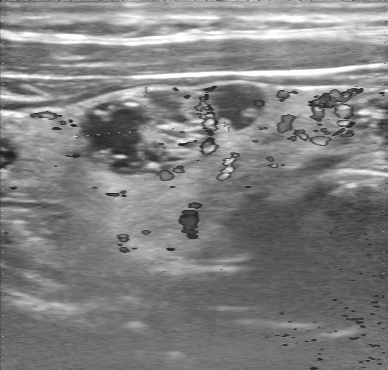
Ultrasound image of the thyroid gland.
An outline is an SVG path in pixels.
The nodule is at M269 96L265 89L243 81L114 92L79 107L65 154L97 171L135 179L161 177L253 133L265 115Z. Needle biopsy: benign.